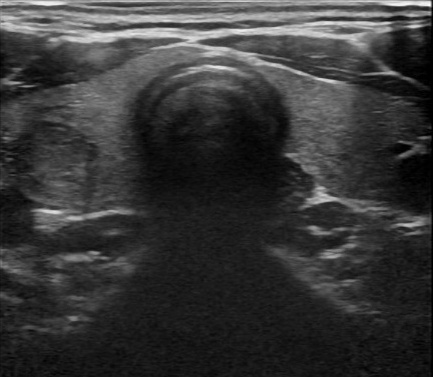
Neck ultrasound showing the thyroid, grey scale.
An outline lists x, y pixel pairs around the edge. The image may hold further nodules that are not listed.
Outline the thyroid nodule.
[27, 101, 18, 127, 11, 133, 1, 134, 0, 190, 14, 189, 34, 205, 60, 211, 66, 216, 86, 214, 100, 164, 95, 115, 73, 104, 50, 100]
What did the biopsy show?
Malignant.